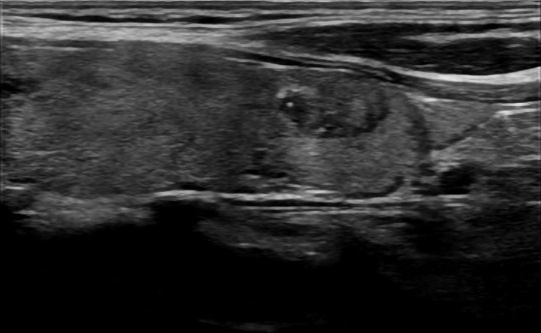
B-mode thyroid ultrasound.
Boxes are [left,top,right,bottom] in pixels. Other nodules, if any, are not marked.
Thyroid nodule: [272,76,390,140]. Its width is about a fifth of the image's. Biopsy result: malignant.